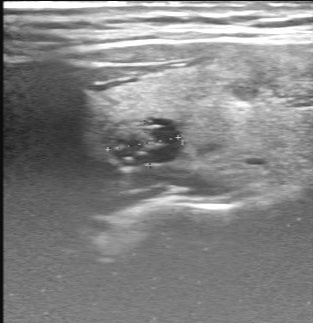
Still image from a thyroid ultrasound examination.
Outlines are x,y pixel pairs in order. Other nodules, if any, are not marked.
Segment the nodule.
[107,134,107,151,121,163,133,166,158,165,170,162,182,151,181,136,177,125,165,119,141,118,114,126]
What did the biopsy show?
It was benign on biopsy.